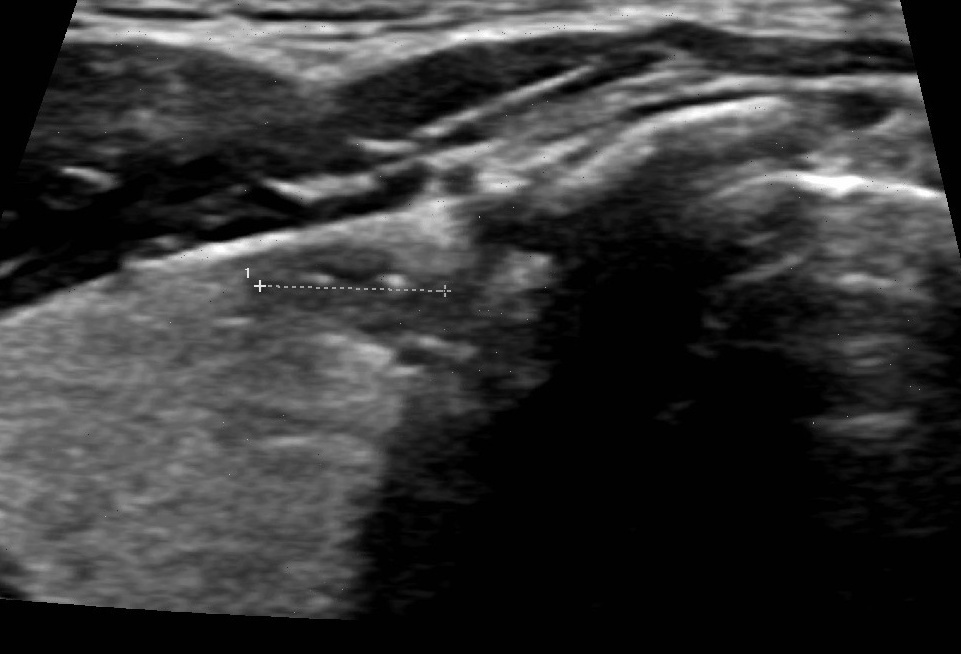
Neck ultrasound showing the thyroid, grey scale.
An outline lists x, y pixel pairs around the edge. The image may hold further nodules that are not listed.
{"nodules": [{"outline": [191, 269, 196, 283, 214, 290, 214, 325, 227, 332, 335, 329, 369, 338, 440, 335, 475, 298, 479, 277, 476, 270, 398, 257, 330, 231, 207, 260]}], "biopsy": "malignant"}